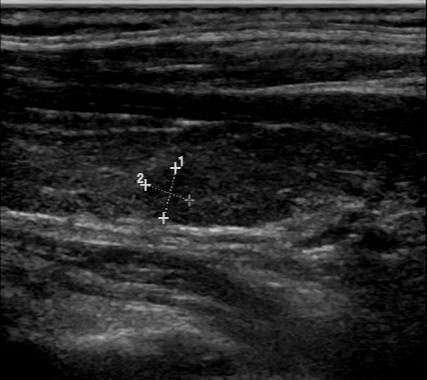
B-mode ultrasound of the thyroid.
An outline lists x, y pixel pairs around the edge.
Ultrasound: A nodule is marked at [146, 169, 142, 176, 142, 190, 146, 212, 159, 222, 173, 224, 188, 223, 192, 211, 203, 201, 208, 191, 208, 176, 176, 164, 159, 165]. Its width is about a sixth of the image's.
Biopsy: benign.